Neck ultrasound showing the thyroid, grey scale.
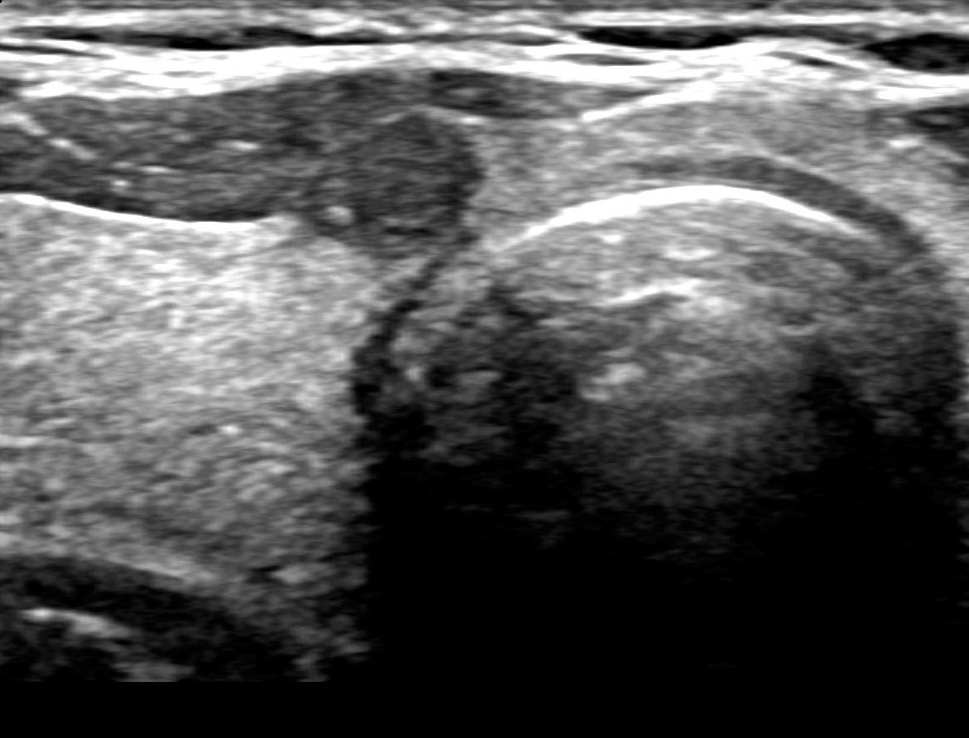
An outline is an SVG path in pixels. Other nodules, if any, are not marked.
Ultrasound: A nodule is marked at M489 175L474 145L445 117L412 111L362 129L331 147L313 167L296 210L314 234L353 245L373 258L403 254L439 242L467 224L469 208Z. It spans about a fifth of the image width.
Biopsy: malignant.